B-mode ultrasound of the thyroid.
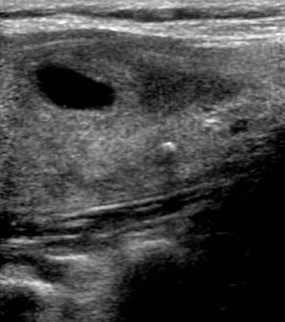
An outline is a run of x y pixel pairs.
Location: 265 83 219 50 151 33 25 42 7 54 10 111 25 130 57 147 122 139 243 107 258 99
Cytology: benign